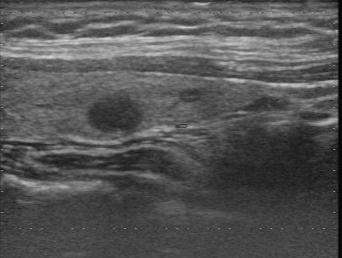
B-mode ultrasound of the thyroid.
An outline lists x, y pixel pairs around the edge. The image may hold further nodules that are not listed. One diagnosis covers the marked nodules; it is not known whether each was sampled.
Nodule 1: [128, 92, 114, 97, 100, 97, 88, 107, 82, 120, 86, 133, 125, 137, 138, 126, 135, 106, 128, 96]
Nodule 2: [175, 93, 176, 103, 187, 106, 200, 103, 201, 93, 199, 88, 185, 86]
Recorded diagnosis: benign (for the image as a whole)